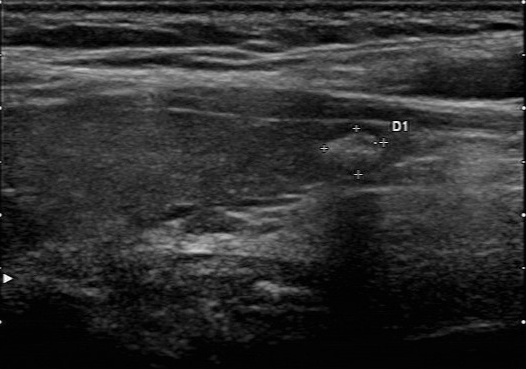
B-mode thyroid ultrasound.
The image carries calipers.
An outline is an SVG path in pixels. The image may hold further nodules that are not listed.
Nodule: M394 144L388 139L372 131L359 129L326 139L318 145L319 159L336 163L356 173L375 172L382 167L390 156Z
Biopsy result: malignant